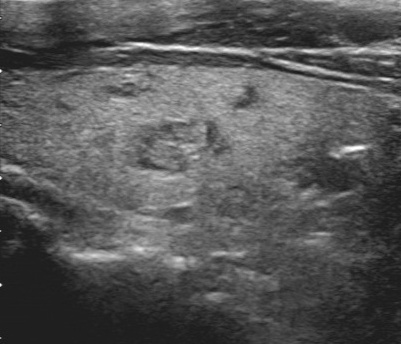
Still image from a thyroid ultrasound examination.
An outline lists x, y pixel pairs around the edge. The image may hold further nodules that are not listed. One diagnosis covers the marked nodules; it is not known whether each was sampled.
{"nodules": [{"outline": [118, 151, 121, 163, 127, 168, 144, 175, 165, 178, 191, 177, 230, 168, 236, 160, 232, 143, 218, 121, 177, 113, 149, 116, 136, 121, 124, 135]}, {"outline": [217, 88, 217, 95, 219, 100, 232, 110, 249, 111, 258, 107, 261, 102, 261, 92, 258, 84, 255, 83, 223, 82]}], "recorded_diagnosis": "malignant"}